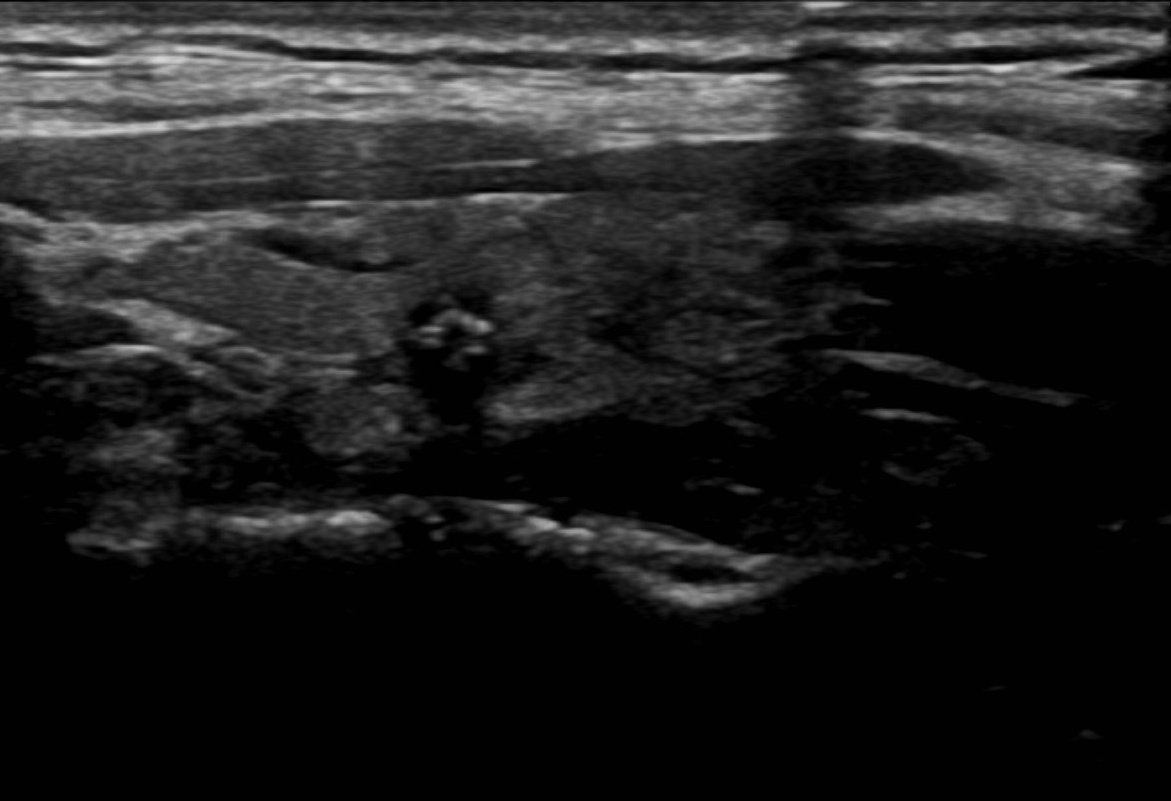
Grey-scale thyroid ultrasound image.
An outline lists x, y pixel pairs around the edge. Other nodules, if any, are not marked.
The nodule is at [415, 297, 402, 325, 402, 344, 415, 355, 435, 365, 464, 367, 492, 360, 506, 339, 499, 302, 478, 283, 447, 274, 430, 283]. It is recorded as malignant.